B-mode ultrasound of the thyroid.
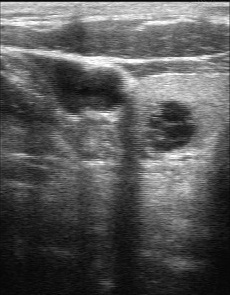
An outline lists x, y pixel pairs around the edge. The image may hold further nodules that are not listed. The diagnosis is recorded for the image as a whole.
{"nodules": [{"outline": [174, 100, 160, 102, 150, 112, 145, 123, 145, 140, 155, 152, 175, 152, 186, 148, 194, 140, 196, 122, 192, 112, 184, 105]}], "recorded_diagnosis": "benign"}